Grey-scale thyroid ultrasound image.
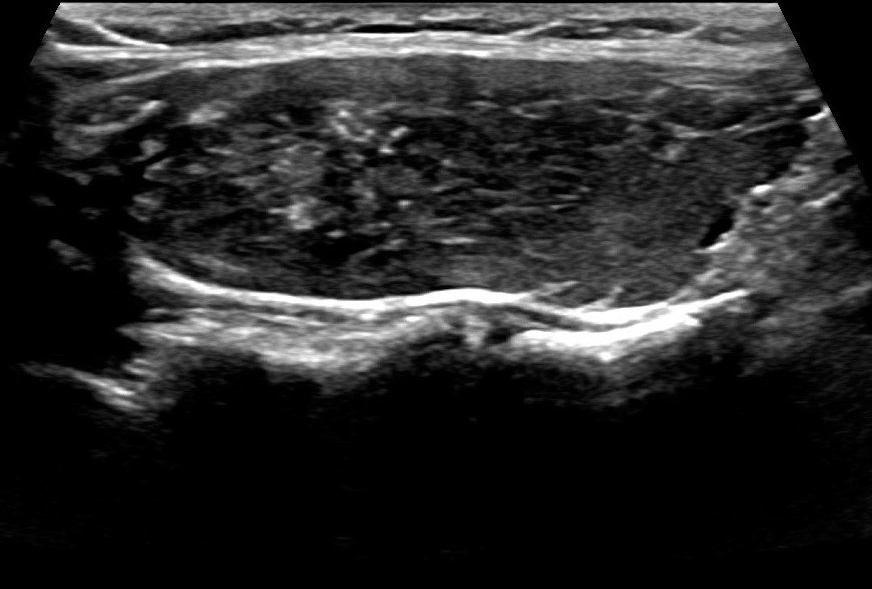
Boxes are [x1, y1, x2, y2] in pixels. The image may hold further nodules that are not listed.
{"nodules": [{"box": [47, 72, 829, 304]}], "biopsy": "malignant"}